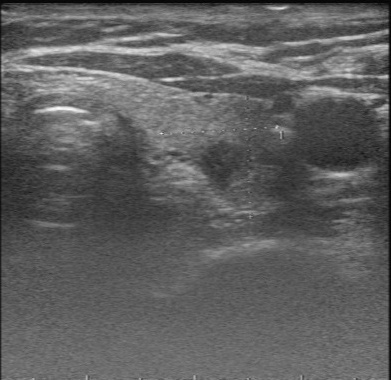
B-mode ultrasound of the thyroid.
The image carries calipers.
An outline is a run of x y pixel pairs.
Findings: A nodule is marked at 244 139 216 135 197 152 197 171 211 191 219 195 229 193 250 182 256 174 259 155 254 145.
Cytology: benign.